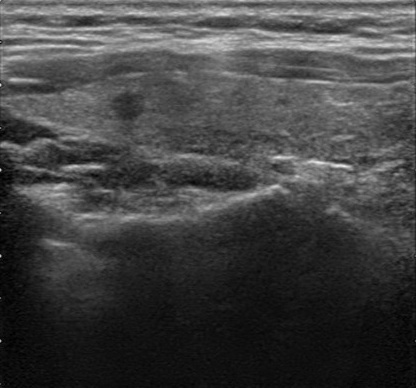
Neck ultrasound showing the thyroid, grey scale.
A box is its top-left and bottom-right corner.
Location: (110, 86), (147, 119)
Diagnosis: malignant